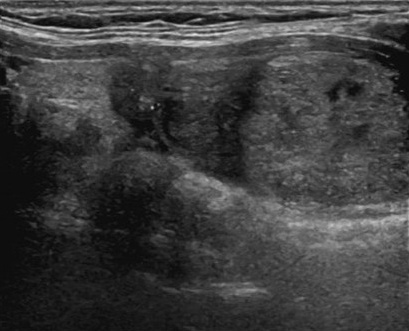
Thyroid sonogram, B-mode.
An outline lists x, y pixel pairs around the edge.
There is a thyroid nodule at [114, 63, 106, 70, 104, 95, 108, 109, 126, 123, 146, 143, 168, 151, 179, 136, 184, 114, 180, 78, 172, 61, 158, 57, 127, 63]. Malignant on needle biopsy.